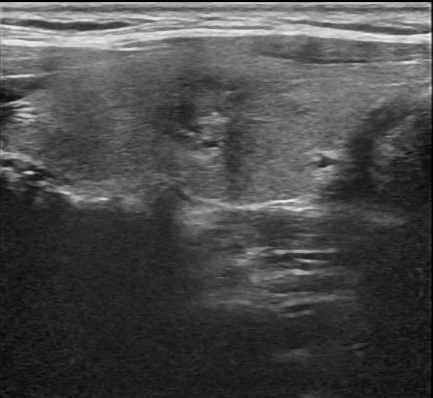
Neck ultrasound showing the thyroid, grey scale.
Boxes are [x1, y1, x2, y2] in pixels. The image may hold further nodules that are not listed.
{"nodules": [{"box": [146, 64, 320, 205]}], "biopsy": "malignant"}